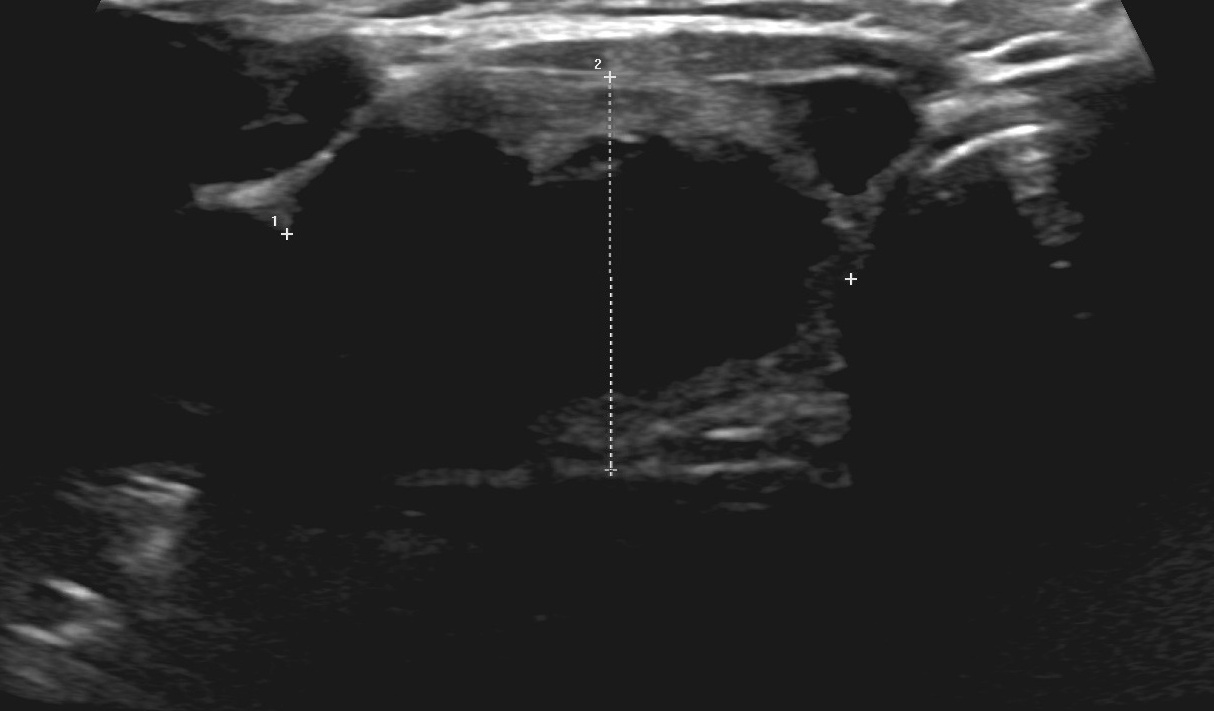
Thyroid sonogram, B-mode.
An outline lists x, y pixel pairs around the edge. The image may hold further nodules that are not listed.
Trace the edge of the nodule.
[925, 115, 861, 72, 568, 72, 432, 89, 294, 180, 281, 221, 299, 322, 336, 396, 380, 435, 547, 488, 653, 473, 743, 428, 815, 353]
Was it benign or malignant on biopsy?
Benign.